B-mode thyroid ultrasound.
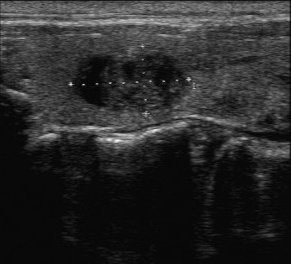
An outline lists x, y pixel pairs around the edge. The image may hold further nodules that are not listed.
{"nodules": [{"outline": [188, 83, 184, 67, 173, 57, 142, 46, 103, 49, 77, 61, 70, 79, 76, 93, 90, 104, 117, 111, 138, 110, 150, 113, 182, 99]}], "biopsy": "benign"}